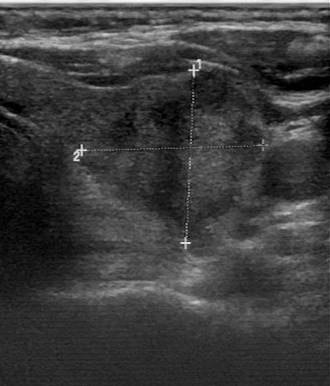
Thyroid sonogram, B-mode.
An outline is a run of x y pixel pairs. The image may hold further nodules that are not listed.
Biopsy-proven malignant nodule at 195 67 146 85 115 116 81 132 75 147 76 173 95 185 108 203 163 224 166 234 184 248 203 241 214 218 226 216 242 199 244 184 267 159 275 140 270 127 256 126 251 120 257 113 242 89. Its width is about three fifths of the image's.